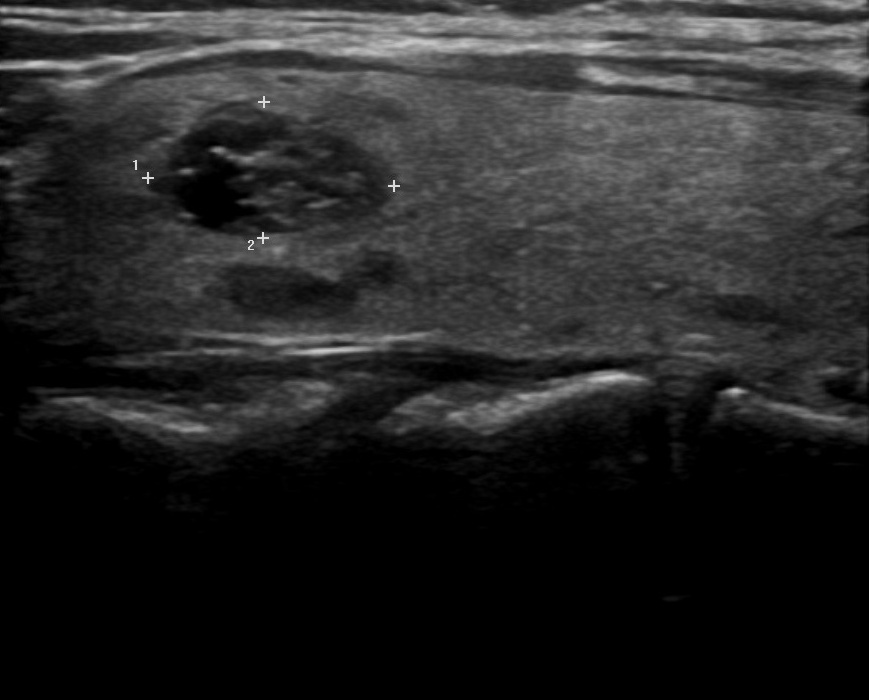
Neck ultrasound showing the thyroid, grey scale.
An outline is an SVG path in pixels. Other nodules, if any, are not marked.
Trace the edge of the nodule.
M152 151L150 182L169 210L197 224L258 240L308 242L374 228L394 208L401 183L388 160L350 129L258 98L228 95L203 103L171 125Z
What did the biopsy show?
Benign.